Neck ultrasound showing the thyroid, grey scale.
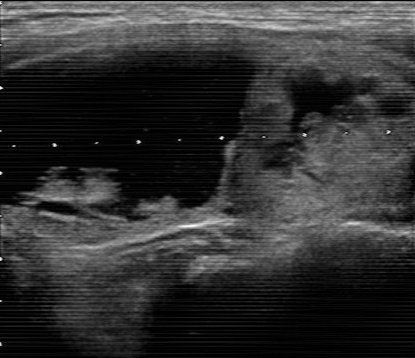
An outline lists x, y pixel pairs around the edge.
A nodule is marked at [0, 81, 5, 201, 66, 216, 289, 215, 377, 205, 401, 188, 415, 89, 398, 66, 325, 40, 251, 34, 88, 41, 13, 60]. Cytology from needle biopsy was benign.